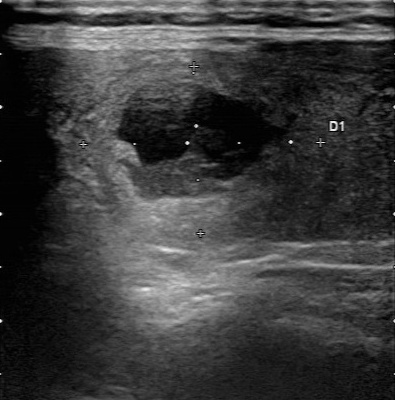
Still image from a thyroid ultrasound examination.
Calipers are visible.
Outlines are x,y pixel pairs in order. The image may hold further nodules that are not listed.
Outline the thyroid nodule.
[101,91,91,118,94,167,108,196,134,223,215,233,252,224,275,202,317,141,316,129,299,111,240,80,152,70,114,80]
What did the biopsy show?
It was benign on biopsy.